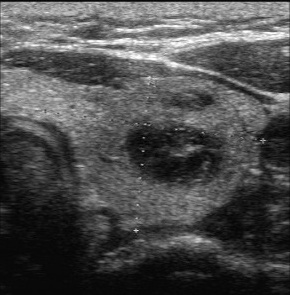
Neck ultrasound showing the thyroid, grey scale.
The image carries calipers.
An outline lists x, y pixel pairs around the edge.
Malignant nodule (needle biopsy): [122, 137, 126, 158, 132, 171, 147, 185, 184, 184, 220, 173, 226, 147, 213, 134, 191, 123, 174, 120, 145, 125].